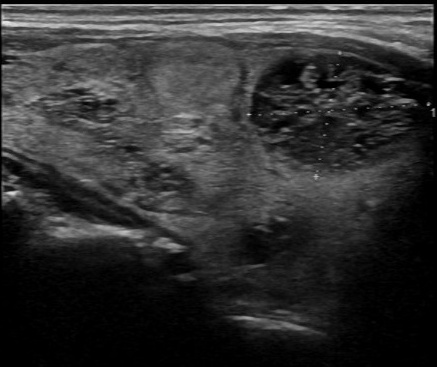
Still image from a thyroid ultrasound examination.
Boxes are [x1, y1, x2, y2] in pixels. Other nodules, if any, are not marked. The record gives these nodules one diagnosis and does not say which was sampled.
Five nodules are marked, from left to right: [42, 50, 136, 144]; [94, 149, 203, 214]; [142, 37, 245, 121]; [202, 186, 326, 306]; [248, 57, 420, 170]. The diagnosis recorded for this image is benign.